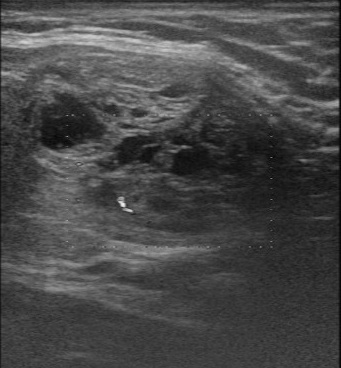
B-mode thyroid ultrasound.
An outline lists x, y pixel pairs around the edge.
Findings: A nodule is marked at [13, 116, 13, 149, 25, 176, 70, 211, 135, 238, 252, 234, 284, 224, 326, 181, 328, 155, 318, 138, 207, 62, 67, 44, 37, 64].
Cytology: benign.